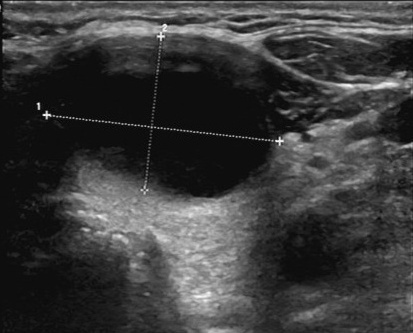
Neck ultrasound showing the thyroid, grey scale.
The image carries calipers.
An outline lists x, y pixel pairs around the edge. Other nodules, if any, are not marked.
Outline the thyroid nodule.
[41, 83, 41, 111, 64, 146, 145, 195, 234, 200, 256, 181, 285, 135, 304, 133, 319, 121, 363, 116, 360, 104, 228, 44, 188, 34, 104, 38, 59, 55]
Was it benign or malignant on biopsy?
Benign.